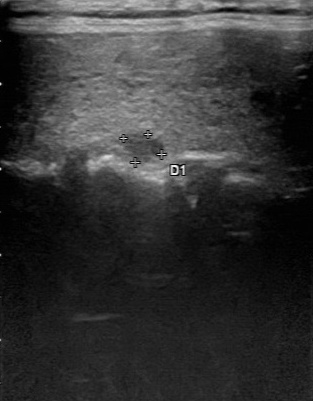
Thyroid sonogram, B-mode.
Calipers are visible.
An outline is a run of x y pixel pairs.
A thyroid nodule, malignant on biopsy, at 118 137 117 149 120 157 125 163 133 167 149 166 154 163 162 162 165 159 165 142 155 136 151 131 146 128 131 128 121 133.